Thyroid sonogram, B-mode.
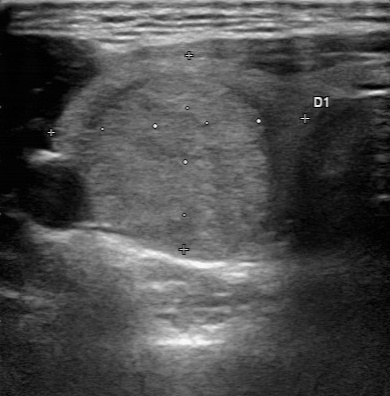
Calipers are visible.
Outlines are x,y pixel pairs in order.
Findings: Thyroid nodule: [102,102,86,126,83,149,91,179,127,221,193,253,218,256,252,245,268,218,272,194,265,121,252,101,199,76,153,75,133,80].
Cytology: benign.